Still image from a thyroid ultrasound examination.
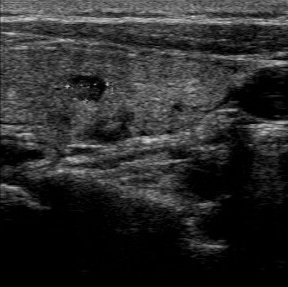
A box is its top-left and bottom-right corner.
A focal thyroid nodule is seen at (64, 72), (106, 101). Its width is about a sixth of the image's. Benign on needle biopsy.